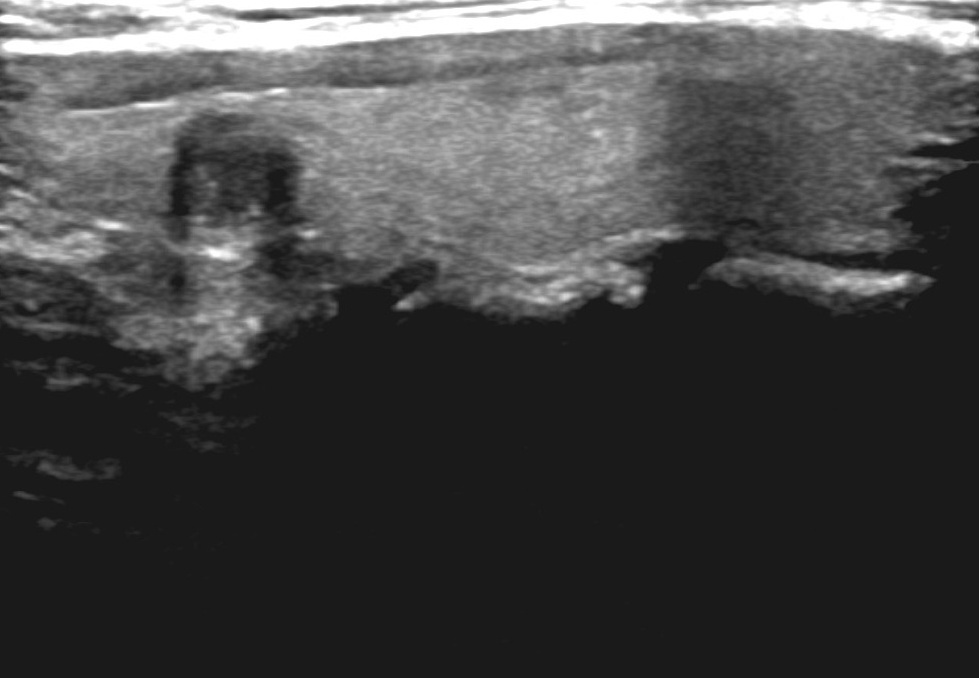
Grey-scale thyroid ultrasound image.
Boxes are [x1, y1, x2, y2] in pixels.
Ultrasound: A focal thyroid nodule is seen at [163, 110, 308, 253].
Biopsy: malignant.